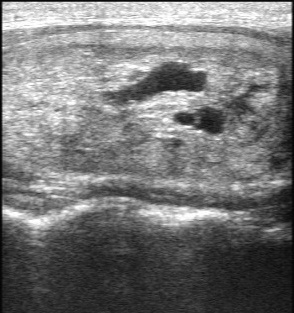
Grey-scale thyroid ultrasound image.
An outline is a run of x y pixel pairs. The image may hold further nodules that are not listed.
Biopsy-proven benign nodule at 8 84 5 132 15 164 118 177 220 173 249 163 267 145 281 96 280 72 265 53 206 41 117 39 44 46 18 61.